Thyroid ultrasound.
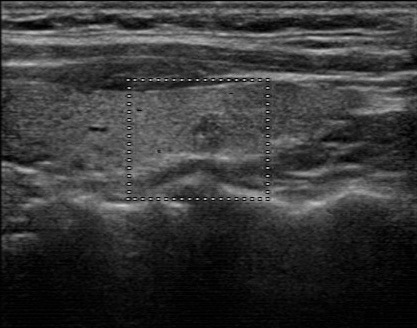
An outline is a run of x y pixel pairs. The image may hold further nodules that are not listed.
Location: 220 111 200 110 189 120 183 132 186 150 201 157 217 152 228 144 228 117
Cytology: malignant